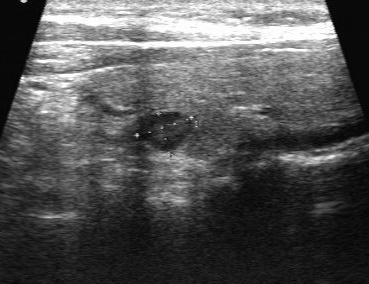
Thyroid sonogram, B-mode.
Calipers are visible.
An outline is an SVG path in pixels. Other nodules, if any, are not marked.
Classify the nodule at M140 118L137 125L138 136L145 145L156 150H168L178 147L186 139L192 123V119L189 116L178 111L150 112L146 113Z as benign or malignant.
Benign.